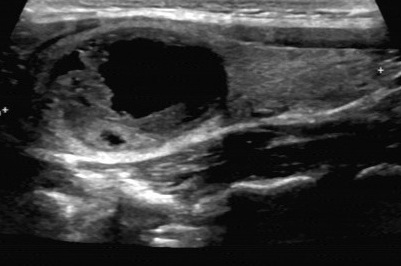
B-mode thyroid ultrasound.
Calipers have been placed.
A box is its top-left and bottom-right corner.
A focal thyroid nodule is seen at (7, 25), (228, 147). Its width is about three fifths of the image's. Cytology from needle biopsy was benign.